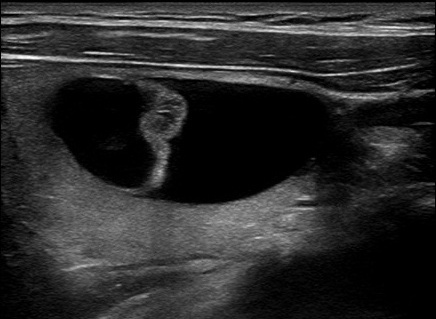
Still image from a thyroid ultrasound examination.
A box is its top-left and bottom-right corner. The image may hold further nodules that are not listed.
A focal thyroid nodule is seen at (41, 72), (339, 208). It spans about two thirds of the image width. Cytology from needle biopsy was benign.